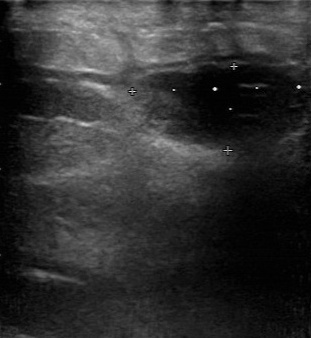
Neck ultrasound showing the thyroid, grey scale.
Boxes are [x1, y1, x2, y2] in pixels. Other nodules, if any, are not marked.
{"nodules": [{"box": [128, 52, 311, 153]}], "biopsy": "benign"}